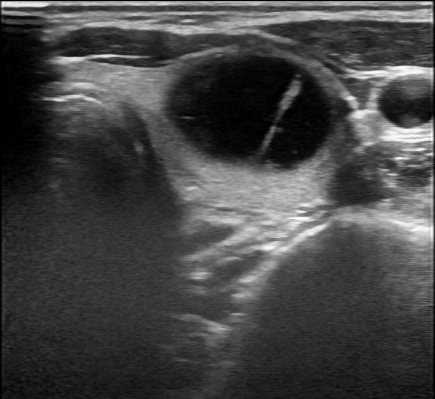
Still image from a thyroid ultrasound examination.
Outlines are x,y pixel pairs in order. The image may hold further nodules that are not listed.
Benign nodule (needle biopsy): [178,70,162,98,164,112,191,144,226,163,267,171,294,170,308,163,330,136,331,116,317,80,286,59,226,51]. Its width is about two fifths of the image's.